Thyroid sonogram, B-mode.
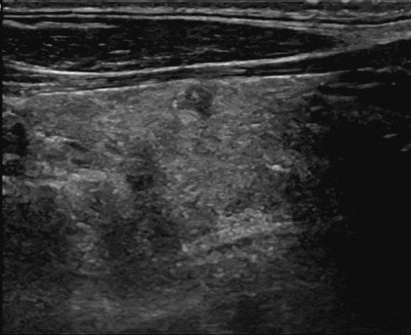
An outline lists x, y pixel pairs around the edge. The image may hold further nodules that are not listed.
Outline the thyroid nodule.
[183, 83, 176, 107, 189, 108, 204, 122, 214, 121, 216, 106, 212, 90, 194, 81]
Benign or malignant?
The diagnosis on record is malignant.